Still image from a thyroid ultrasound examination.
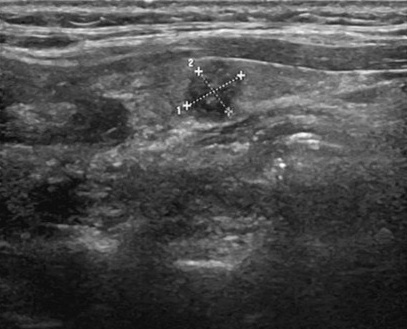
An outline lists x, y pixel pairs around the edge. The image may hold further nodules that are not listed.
{"nodules": [{"outline": [200, 59, 194, 66, 187, 69, 188, 84, 182, 94, 182, 105, 177, 114, 178, 117, 192, 119, 206, 125, 228, 125, 240, 119, 244, 112, 240, 106, 244, 98, 243, 88, 250, 83, 250, 74, 246, 69, 238, 67, 234, 60, 224, 58]}], "biopsy": "malignant"}